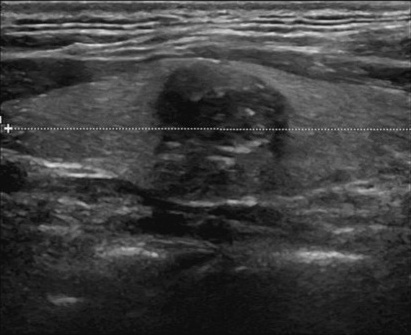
Neck ultrasound showing the thyroid, grey scale.
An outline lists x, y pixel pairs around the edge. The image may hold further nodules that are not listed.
{"nodules": [{"outline": [167, 75, 142, 106, 153, 122, 146, 163, 148, 193, 194, 200, 262, 197, 276, 187, 291, 113, 289, 100, 270, 83, 232, 67, 202, 65]}], "biopsy": "malignant"}